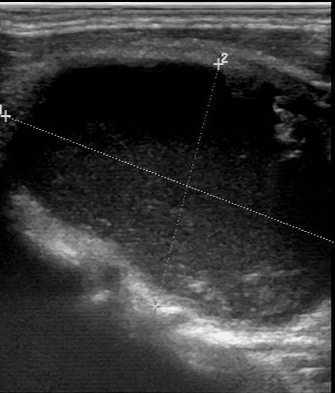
B-mode thyroid ultrasound.
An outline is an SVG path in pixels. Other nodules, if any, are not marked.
Finding: A focal thyroid nodule is seen at M22 93L8 129L19 186L68 234L104 251L151 304L221 329H274L322 305L333 256L331 129L317 95L249 64L176 53L58 65Z.
Biopsy outcome: benign.